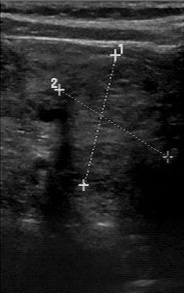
B-mode ultrasound of the thyroid.
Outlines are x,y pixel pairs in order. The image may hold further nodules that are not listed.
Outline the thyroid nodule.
[87,61,77,66,69,84,66,104,70,140,84,187,103,199,123,196,170,169,174,153,170,97,155,72,134,62]
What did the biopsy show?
Benign.